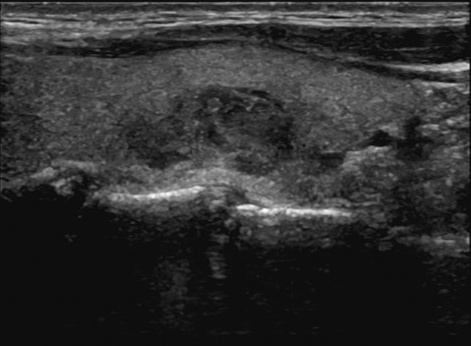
Still image from a thyroid ultrasound examination.
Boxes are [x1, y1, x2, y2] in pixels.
Malignant nodule (needle biopsy): [113, 82, 302, 180].